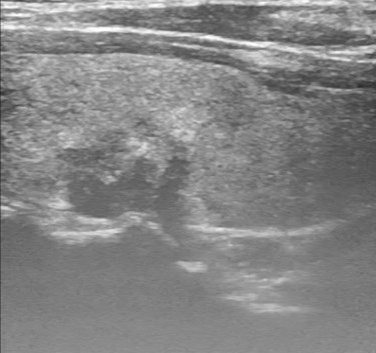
Thyroid sonogram, B-mode.
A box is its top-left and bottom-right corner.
The nodule is at (56, 115), (186, 218). Cytology from needle biopsy was benign.